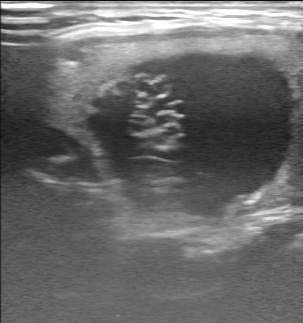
Thyroid sonogram, B-mode.
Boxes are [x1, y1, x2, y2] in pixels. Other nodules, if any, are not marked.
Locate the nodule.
[67, 48, 300, 222]
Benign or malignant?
Benign on needle biopsy.